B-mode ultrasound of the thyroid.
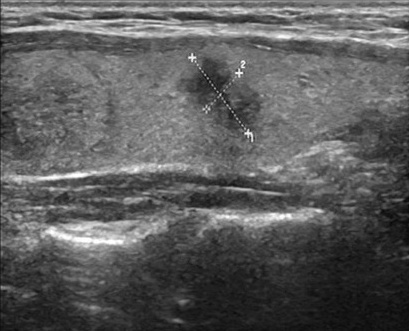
The image carries calipers.
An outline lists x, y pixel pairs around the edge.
A focal thyroid nodule is seen at [173, 79, 183, 97, 200, 104, 233, 137, 243, 138, 253, 132, 262, 113, 258, 97, 254, 90, 232, 82, 228, 72, 216, 62, 201, 57, 198, 72]. It was malignant on biopsy.